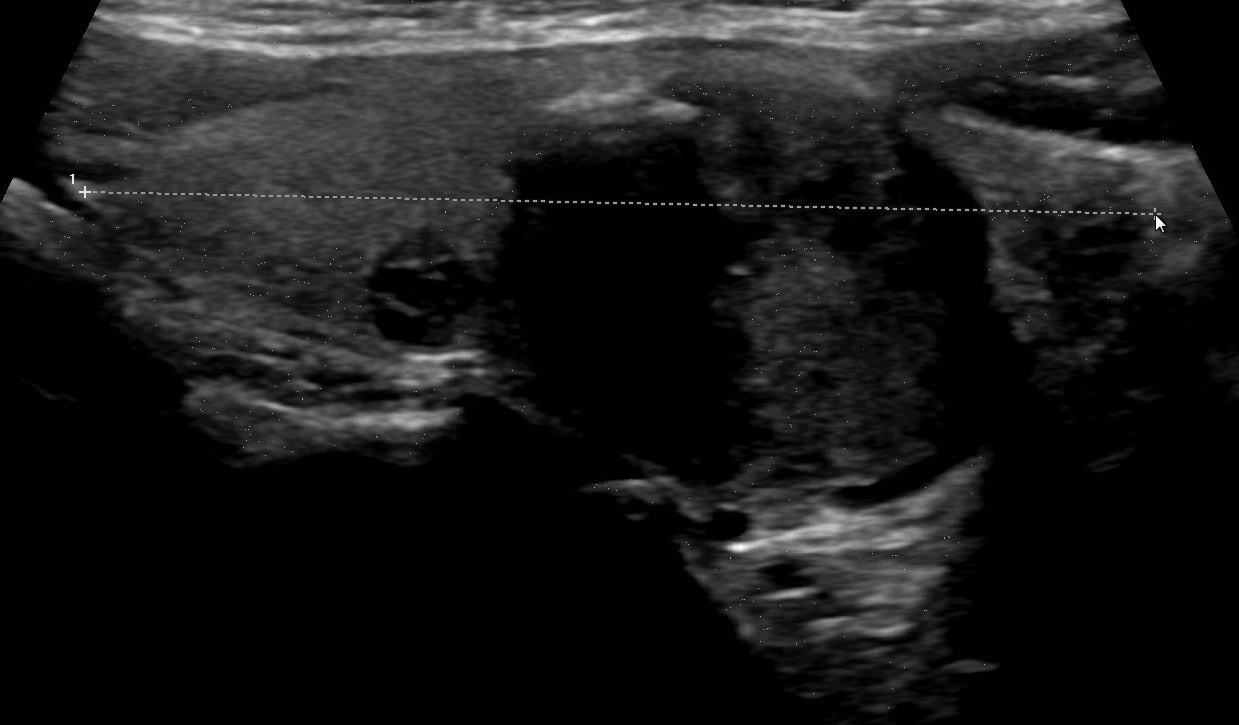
B-mode ultrasound of the thyroid.
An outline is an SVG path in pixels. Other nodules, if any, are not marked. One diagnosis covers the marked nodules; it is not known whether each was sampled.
Ultrasound: There are two marked nodules (left to right): M382 254L361 292L359 315L367 331L407 347L445 352L477 344L469 259L446 236L432 229H423Z; M490 157L501 187L479 295L490 363L566 436L682 486L798 512L909 502L975 451L1014 367L1000 217L955 161L686 74L589 98L562 127Z.
Diagnosis: malignant, recorded for the image as a whole.